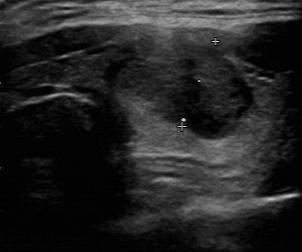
B-mode ultrasound of the thyroid.
Calipers are visible.
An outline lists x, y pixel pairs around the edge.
A nodule is marked at [101, 64, 97, 74, 105, 87, 202, 143, 219, 143, 233, 138, 251, 106, 252, 92, 239, 65, 232, 58, 207, 47, 146, 46, 130, 49].